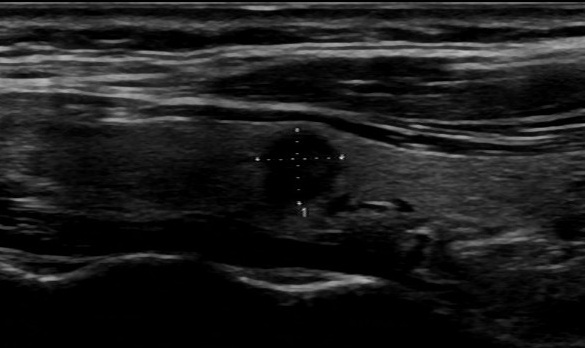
Grey-scale thyroid ultrasound image.
Calipers have been placed.
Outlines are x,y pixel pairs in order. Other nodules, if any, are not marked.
There is a thyroid nodule at [267,134,255,146,254,161,258,177,271,199,290,206,308,205,326,199,338,186,344,157,338,144,328,134,319,130,298,127]. Needle biopsy: malignant.